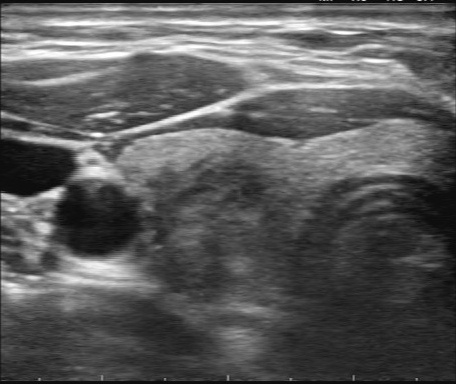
Still image from a thyroid ultrasound examination.
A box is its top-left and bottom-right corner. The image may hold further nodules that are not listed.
Findings: There is a thyroid nodule at (129, 148), (305, 307). Its width is about two fifths of the image's.
Cytology: malignant.